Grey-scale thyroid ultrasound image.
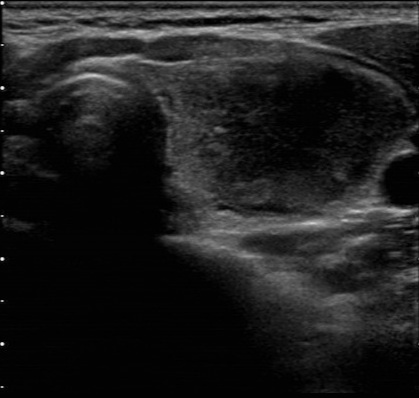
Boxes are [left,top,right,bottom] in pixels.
A focal thyroid nodule is seen at [185,63,407,216]. Biopsy result: benign.